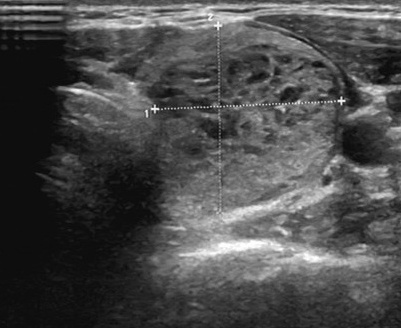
Thyroid sonogram, B-mode.
The image carries calipers.
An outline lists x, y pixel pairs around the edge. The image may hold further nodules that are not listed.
A focal thyroid nodule is seen at [326, 60, 307, 48, 267, 42, 188, 54, 145, 84, 162, 157, 182, 191, 203, 209, 257, 206, 323, 172, 347, 129, 346, 90]. Biopsy result: benign.